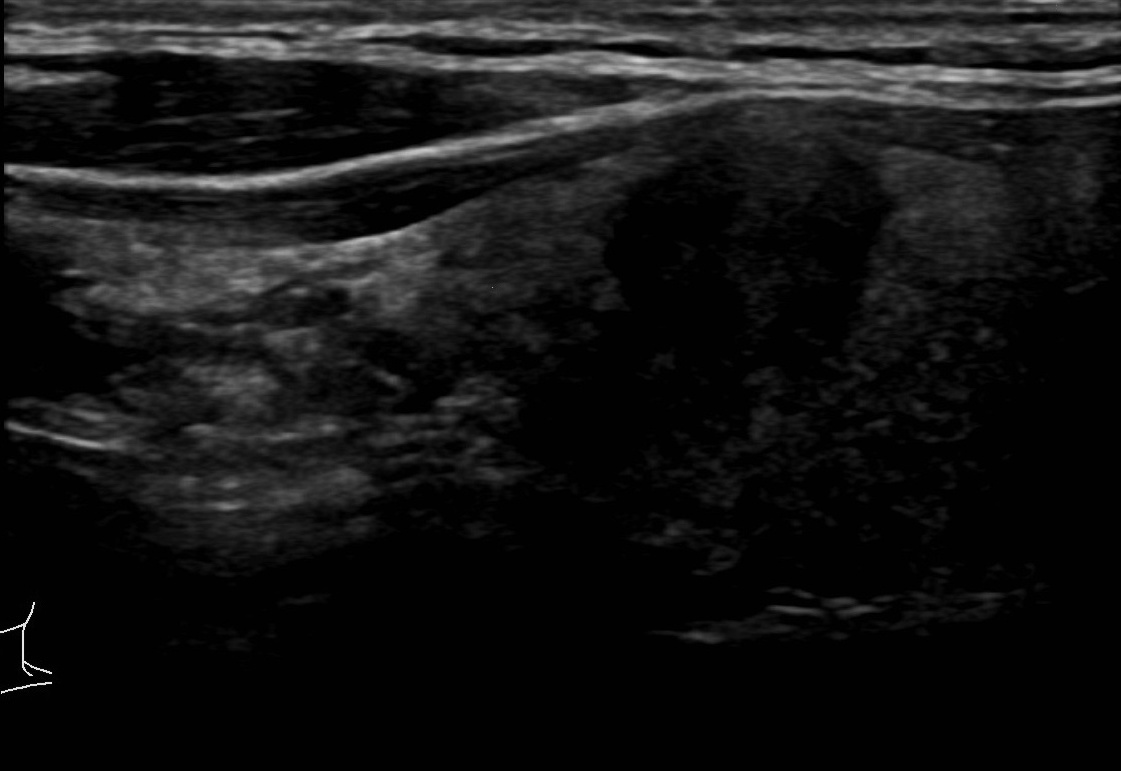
B-mode ultrasound of the thyroid.
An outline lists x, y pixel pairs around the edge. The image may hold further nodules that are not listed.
{"nodules": [{"outline": [852, 152, 812, 143, 717, 143, 654, 166, 588, 221, 599, 273, 637, 347, 679, 401, 723, 439, 817, 414, 888, 355, 884, 264, 891, 221, 879, 171]}], "biopsy": "malignant"}